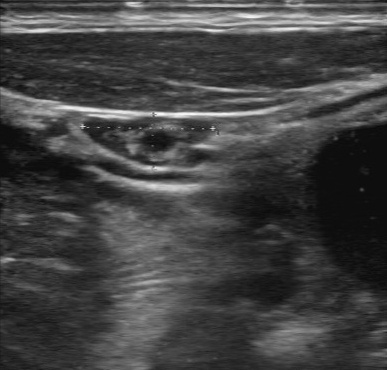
Grey-scale thyroid ultrasound image.
Calipers have been placed.
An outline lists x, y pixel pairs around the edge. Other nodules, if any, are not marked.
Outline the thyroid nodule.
[239, 130, 238, 123, 230, 117, 203, 113, 90, 114, 81, 123, 85, 133, 113, 156, 140, 173, 193, 175, 221, 162, 232, 151]
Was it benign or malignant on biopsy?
Benign.